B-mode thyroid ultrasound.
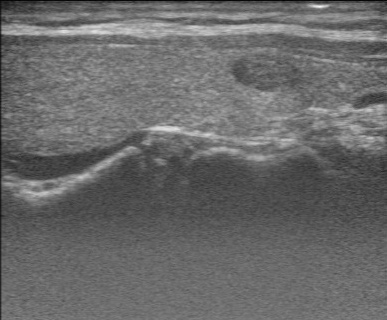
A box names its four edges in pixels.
A thyroid nodule, benign on biopsy, at left=235, top=52, right=299, bottom=90.